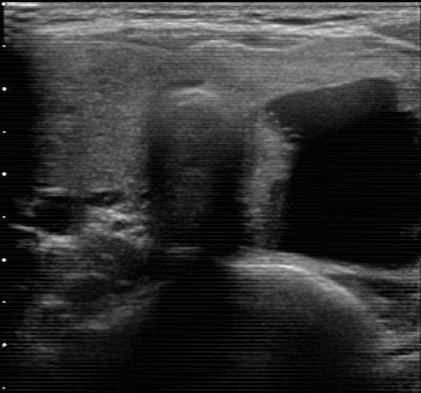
Thyroid sonogram, B-mode.
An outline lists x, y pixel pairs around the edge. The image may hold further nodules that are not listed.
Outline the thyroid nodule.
[263, 104, 252, 116, 247, 152, 250, 204, 263, 245, 290, 258, 383, 272, 420, 266, 421, 115, 403, 103, 394, 82, 359, 75]
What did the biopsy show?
Biopsy result: benign.